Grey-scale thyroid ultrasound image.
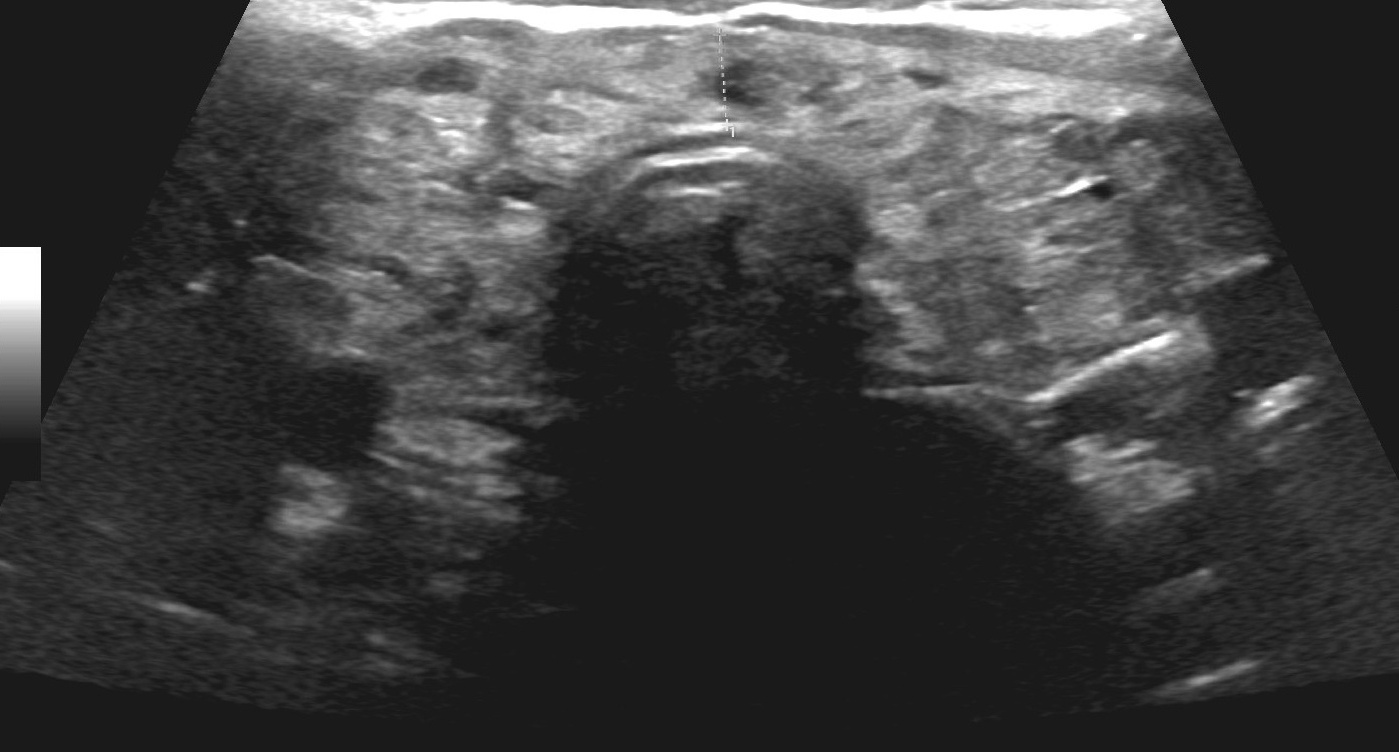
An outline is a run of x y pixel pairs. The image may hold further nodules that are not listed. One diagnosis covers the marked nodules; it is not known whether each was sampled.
nodule 1: 663 115 652 93 615 80 417 93 353 107 312 141 288 177 250 280 275 316 359 349 457 331 512 288 560 201 653 137
nodule 2: 716 96 745 109 790 111 830 107 852 87 837 59 776 52 740 59 718 69
nodule 3: 848 119 844 145 863 195 863 281 891 345 965 379 1015 381 1092 365 1155 329 1169 300 1153 231 1128 164 1101 130 1060 108 993 108 946 95 870 101
diagnosis: benign (for the image as a whole)